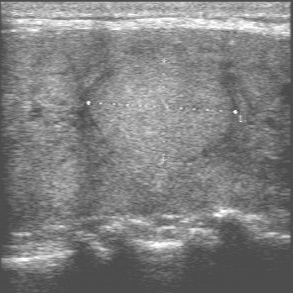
B-mode thyroid ultrasound.
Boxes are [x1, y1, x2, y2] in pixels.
Finding: Thyroid nodule: [83, 60, 237, 164].
Biopsy outcome: benign.